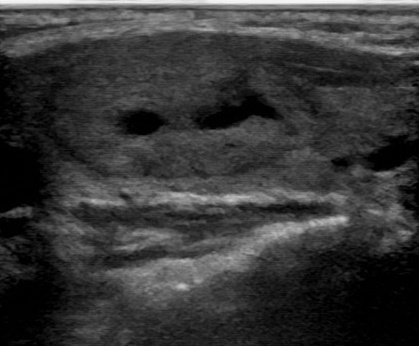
Thyroid sonogram, B-mode.
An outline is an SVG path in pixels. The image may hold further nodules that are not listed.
Findings: Thyroid nodule: M44 123L60 153L125 185L262 172L318 143L309 95L236 53L143 36L78 59L57 75Z.
Cytology: benign.